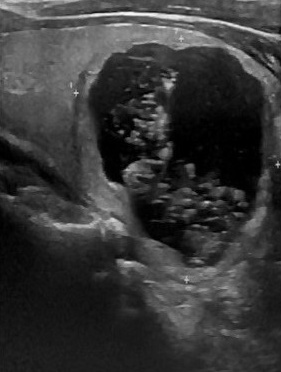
Still image from a thyroid ultrasound examination.
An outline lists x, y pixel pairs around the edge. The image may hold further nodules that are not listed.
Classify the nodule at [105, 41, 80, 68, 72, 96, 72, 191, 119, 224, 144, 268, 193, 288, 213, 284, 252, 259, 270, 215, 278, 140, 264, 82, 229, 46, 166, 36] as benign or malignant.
Benign.